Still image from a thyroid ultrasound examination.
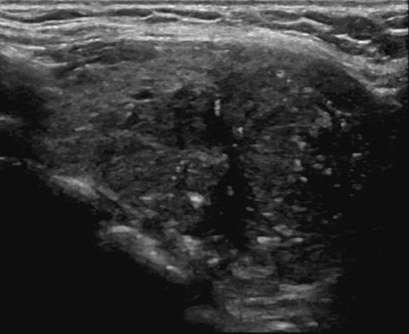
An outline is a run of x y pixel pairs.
Malignant nodule (needle biopsy): 282 66 207 68 171 83 148 75 130 81 59 141 52 166 113 203 180 270 221 297 285 297 301 285 324 285 343 273 352 198 379 152 363 115 294 81.